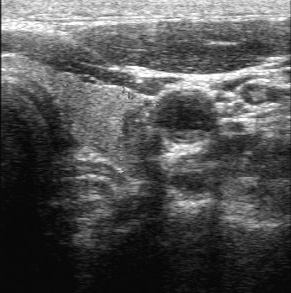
Still image from a thyroid ultrasound examination.
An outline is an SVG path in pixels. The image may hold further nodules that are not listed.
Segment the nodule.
M135 98L126 105L122 113L116 146L117 164L127 177L153 186L165 187L172 183L174 177L166 157L172 144L160 119L158 99L152 96L143 99Z
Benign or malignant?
Malignant.